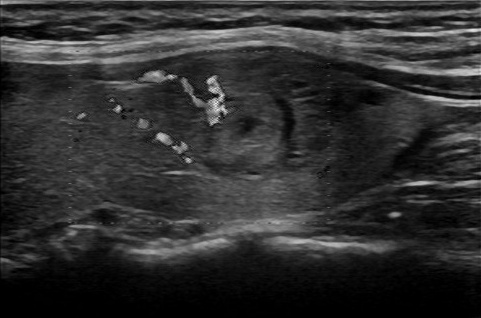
Thyroid ultrasound.
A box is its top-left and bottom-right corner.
Location: (211, 89), (286, 170)
Cytology: benign